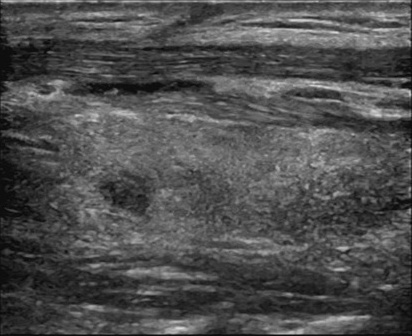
B-mode thyroid ultrasound.
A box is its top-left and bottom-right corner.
There is a thyroid nodule at (100, 172), (153, 216). Biopsy result: malignant.